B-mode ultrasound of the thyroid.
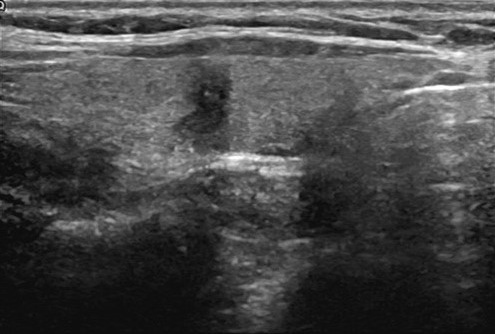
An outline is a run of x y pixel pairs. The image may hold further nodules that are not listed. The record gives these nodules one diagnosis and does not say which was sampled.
A lobed area that may be several touching nodules is marked at 214 57 192 59 174 74 173 84 186 107 182 115 166 129 175 140 191 148 203 159 230 154 233 147 230 111 236 88 236 75 233 70 235 63. One diagnosis is recorded for this image: malignant.